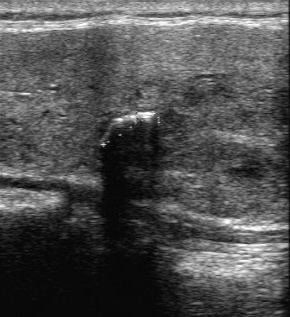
B-mode ultrasound of the thyroid.
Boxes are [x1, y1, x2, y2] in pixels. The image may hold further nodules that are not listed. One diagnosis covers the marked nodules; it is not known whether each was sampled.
There are two marked nodules (left to right): [95, 106, 162, 149]; [154, 132, 277, 217]. One diagnosis is recorded for this image: benign.